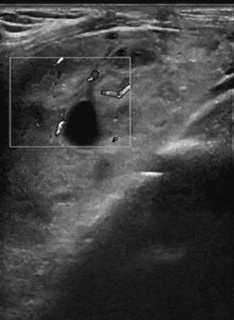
Ultrasound image of the thyroid gland.
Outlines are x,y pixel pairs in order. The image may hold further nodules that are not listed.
Thyroid nodule: [165,45,150,39,133,38,104,52,93,67,83,94,61,125,59,137,64,144,72,149,83,149,105,139,143,134,159,127,182,101,188,86]. It spans about three fifths of the image width. Benign on needle biopsy.